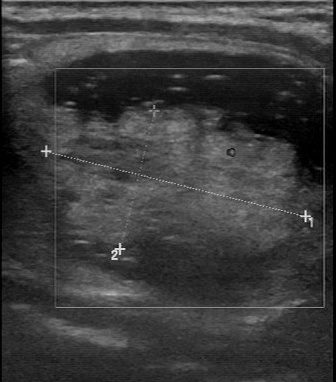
Still image from a thyroid ultrasound examination.
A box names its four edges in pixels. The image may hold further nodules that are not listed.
Ultrasound: The nodule is at left=15, top=49, right=332, bottom=303.
Biopsy: benign.